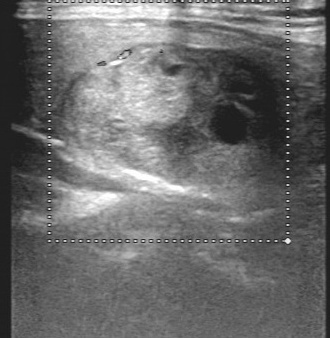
Still image from a thyroid ultrasound examination.
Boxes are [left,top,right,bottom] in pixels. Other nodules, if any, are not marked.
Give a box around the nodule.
[59,48,310,187]
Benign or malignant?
Benign.